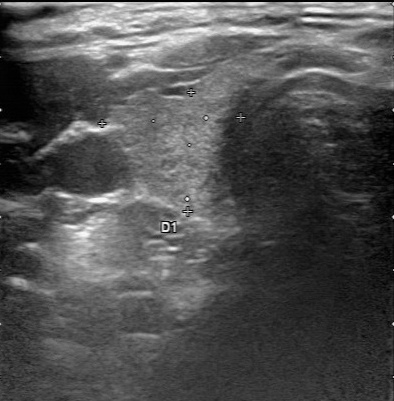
Neck ultrasound showing the thyroid, grey scale.
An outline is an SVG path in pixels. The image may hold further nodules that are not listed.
nodule: M273 65L280 70H299L317 67L361 80L366 72L362 61L354 55L336 48L285 51L275 55Z
biopsy: malignant